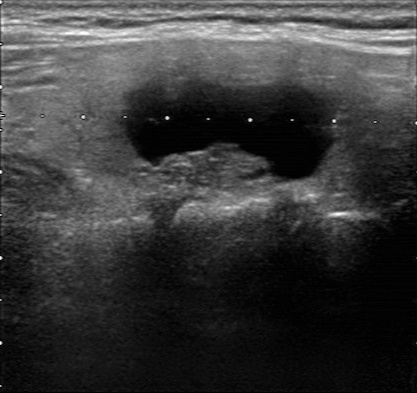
Grey-scale thyroid ultrasound image.
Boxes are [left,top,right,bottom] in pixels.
There is a thyroid nodule at [120,77,339,191]. Benign on needle biopsy.